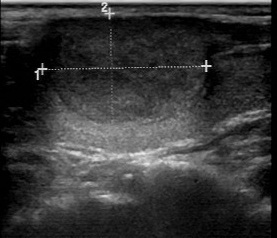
Still image from a thyroid ultrasound examination.
Calipers are visible.
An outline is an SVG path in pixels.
A thyroid nodule, benign on biopsy, at M40 53L44 76L67 107L102 122L157 123L190 107L201 94L206 80L204 45L193 30L176 20L79 19L51 31Z.